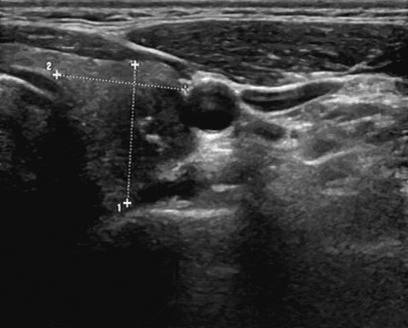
B-mode thyroid ultrasound.
The image carries calipers.
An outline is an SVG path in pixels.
Ultrasound: Thyroid nodule: M148 72L135 80L117 82L89 107L70 115L68 126L77 131L83 150L78 169L84 181L96 187L98 214L135 211L157 176L199 150L181 90Z.
Biopsy: malignant.